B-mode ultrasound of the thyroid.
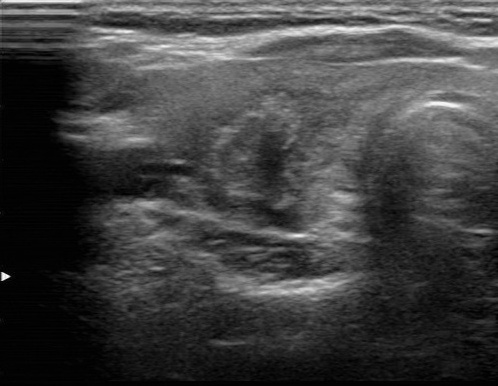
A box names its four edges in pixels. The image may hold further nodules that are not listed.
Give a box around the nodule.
left=164, top=83, right=388, bottom=236
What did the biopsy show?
Needle biopsy: malignant.